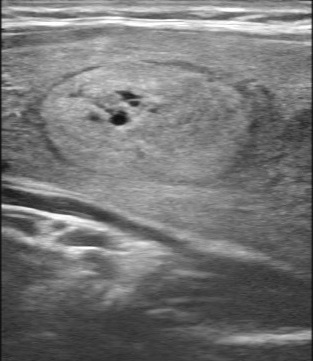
Still image from a thyroid ultrasound examination.
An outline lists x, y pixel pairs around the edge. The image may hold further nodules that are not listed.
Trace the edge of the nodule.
[38, 109, 45, 138, 73, 167, 173, 180, 205, 180, 226, 174, 247, 151, 255, 123, 254, 103, 241, 84, 194, 66, 130, 59, 90, 66, 61, 79, 44, 92]
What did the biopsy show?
Benign.